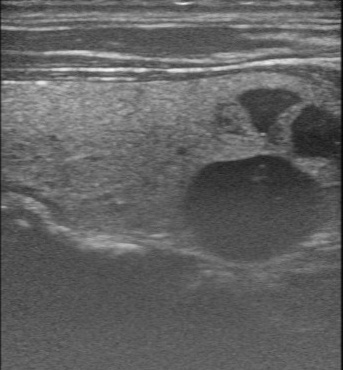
Grey-scale thyroid ultrasound image.
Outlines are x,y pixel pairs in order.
A focal thyroid nodule is seen at [285,90,256,90,239,97,217,116,186,162,186,215,203,245,227,260,253,262,278,253,322,227,332,211,338,157,334,132,318,107]. Needle biopsy: benign.